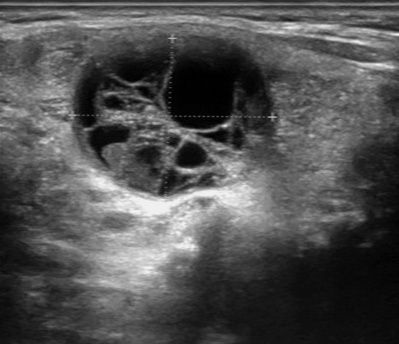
Still image from a thyroid ultrasound examination.
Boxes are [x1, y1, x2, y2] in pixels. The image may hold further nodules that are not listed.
{"nodules": [{"box": [70, 34, 279, 199]}], "biopsy": "benign"}